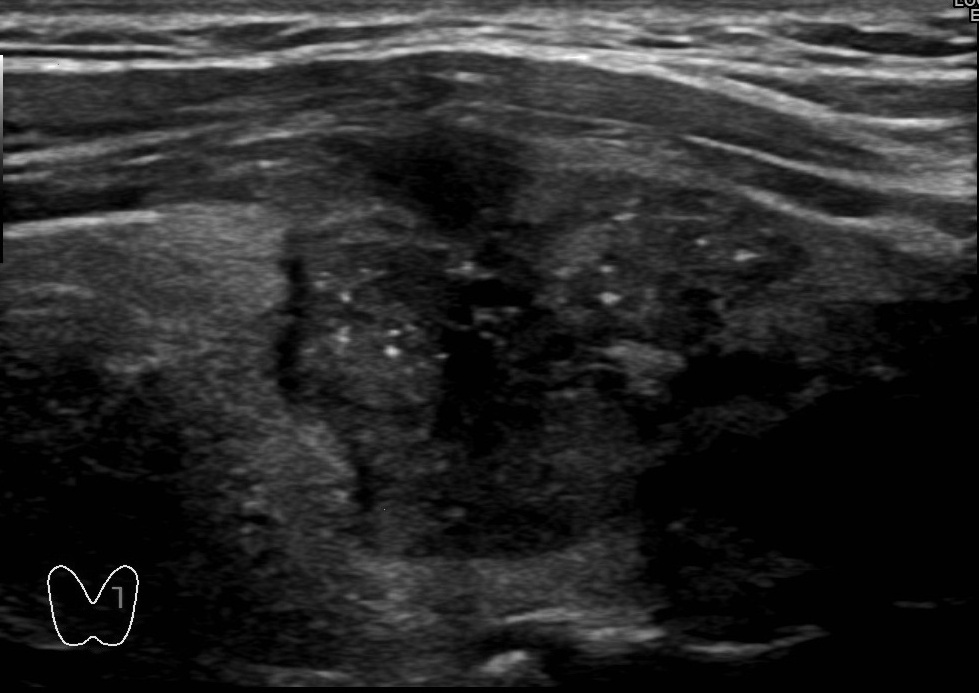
B-mode thyroid ultrasound.
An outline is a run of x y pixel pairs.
Nodule: 858 313 749 207 681 211 676 194 513 237 310 212 288 244 275 355 282 386 335 447 335 499 365 546 529 542 629 526 733 424 873 373
Biopsy result: malignant